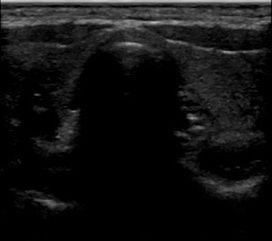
B-mode thyroid ultrasound.
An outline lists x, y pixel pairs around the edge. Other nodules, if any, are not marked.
{"nodules": [{"outline": [5, 52, 0, 61, 2, 75, 1, 115, 4, 128, 19, 140, 29, 142, 49, 140, 61, 130, 63, 117, 57, 104, 67, 79, 66, 71, 57, 63, 54, 55, 32, 50]}], "biopsy": "malignant"}